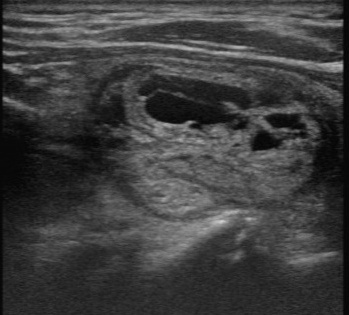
Grey-scale thyroid ultrasound image.
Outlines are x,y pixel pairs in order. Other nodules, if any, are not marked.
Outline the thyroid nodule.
[92,103,91,136,99,170,137,204,171,218,188,219,237,206,292,204,311,184,318,166,321,124,312,107,287,89,254,77,134,62,116,70]
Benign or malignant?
Benign.